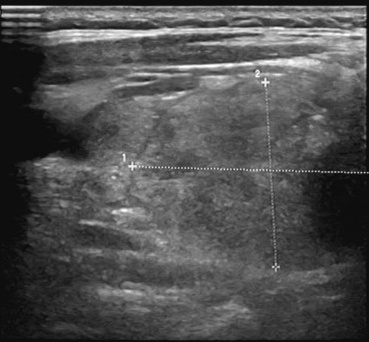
B-mode thyroid ultrasound.
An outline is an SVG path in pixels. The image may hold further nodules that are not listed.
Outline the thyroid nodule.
M98 112L97 156L107 180L187 248L241 267L279 273L306 269L332 258L359 217L364 133L331 88L296 71L197 74L119 93Z
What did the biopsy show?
Needle biopsy: benign.